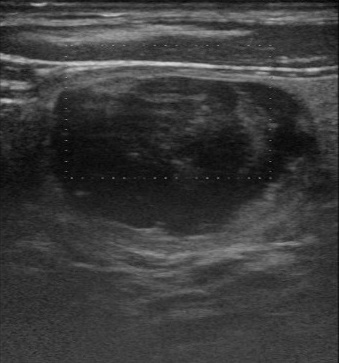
Ultrasound image of the thyroid gland.
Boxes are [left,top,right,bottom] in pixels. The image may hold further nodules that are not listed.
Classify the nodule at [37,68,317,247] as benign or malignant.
Benign.